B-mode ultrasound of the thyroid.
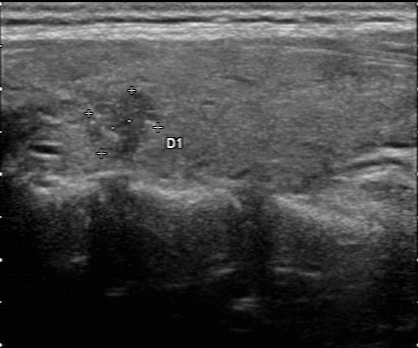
The image carries calipers.
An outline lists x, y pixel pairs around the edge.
Findings: A focal thyroid nodule is seen at [75, 83, 74, 91, 83, 101, 81, 121, 91, 152, 101, 161, 111, 165, 129, 164, 144, 146, 152, 124, 163, 121, 164, 114, 152, 96, 132, 85, 115, 91, 91, 90, 83, 81]. Its width is about a fifth of the image's.
Cytology: malignant.